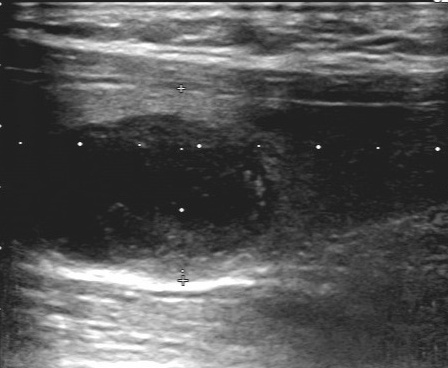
Still image from a thyroid ultrasound examination.
The image carries calipers.
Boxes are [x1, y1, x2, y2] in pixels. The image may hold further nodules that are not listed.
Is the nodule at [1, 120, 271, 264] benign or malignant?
Needle biopsy: benign.